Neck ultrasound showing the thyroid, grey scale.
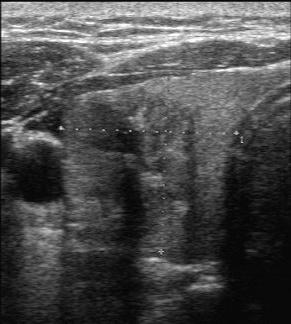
Calipers are visible.
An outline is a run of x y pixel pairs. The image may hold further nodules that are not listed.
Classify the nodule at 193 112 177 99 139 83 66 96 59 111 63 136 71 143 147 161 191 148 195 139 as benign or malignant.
Needle biopsy: malignant.